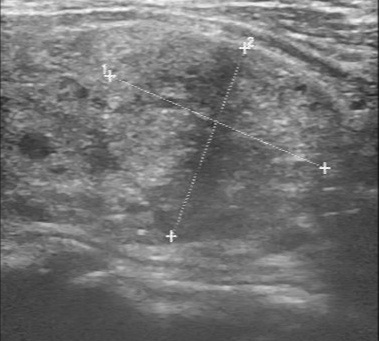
Thyroid sonogram, B-mode.
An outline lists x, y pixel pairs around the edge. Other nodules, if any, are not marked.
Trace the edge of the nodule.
[110, 76, 100, 126, 103, 160, 143, 199, 165, 236, 196, 243, 271, 242, 311, 222, 331, 168, 334, 121, 327, 100, 303, 77, 260, 53, 212, 41, 149, 49]
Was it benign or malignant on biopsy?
Cytology from needle biopsy was benign.